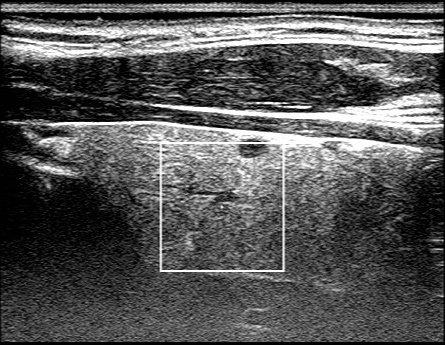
Still image from a thyroid ultrasound examination.
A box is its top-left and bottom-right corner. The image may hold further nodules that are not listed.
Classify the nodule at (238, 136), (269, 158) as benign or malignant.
It is recorded as benign.